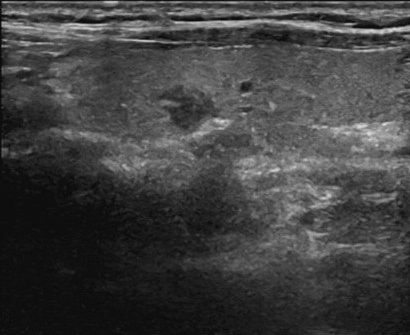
Thyroid sonogram, B-mode.
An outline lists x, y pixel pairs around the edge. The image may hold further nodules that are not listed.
{"nodules": [{"outline": [149, 84, 147, 94, 150, 100, 167, 118, 170, 125, 178, 135, 193, 136, 209, 121, 221, 118, 221, 106, 212, 97, 210, 92, 201, 83, 189, 81, 173, 84]}], "biopsy": "malignant"}